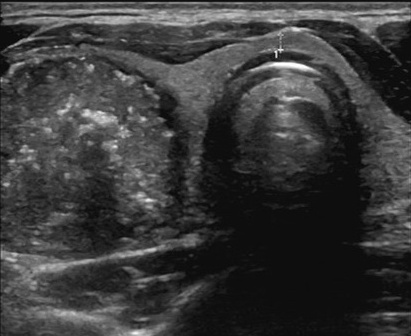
B-mode ultrasound of the thyroid.
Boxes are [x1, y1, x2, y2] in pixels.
Thyroid nodule: [0, 47, 207, 263]. Its width is about half of the image's. Malignant on needle biopsy.